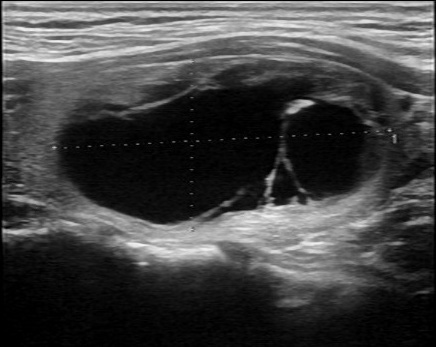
B-mode thyroid ultrasound.
The image carries calipers.
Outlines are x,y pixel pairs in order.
nodule: [53,136,55,168,69,189,106,211,183,228,345,204,384,179,397,151,397,127,370,78,327,65,258,59,151,63,121,71,80,96]
biopsy: benign